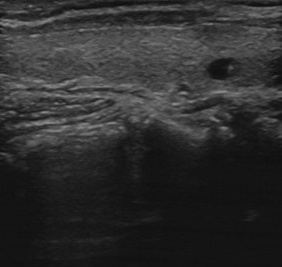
Neck ultrasound showing the thyroid, grey scale.
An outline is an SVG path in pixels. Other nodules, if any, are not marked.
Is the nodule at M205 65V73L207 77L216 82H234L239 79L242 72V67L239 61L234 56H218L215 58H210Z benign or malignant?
Benign.